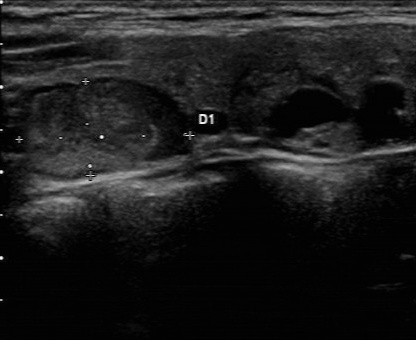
Thyroid sonogram, B-mode.
Calipers have been placed.
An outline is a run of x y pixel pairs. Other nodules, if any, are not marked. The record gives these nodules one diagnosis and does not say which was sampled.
Ultrasound: A lobed area that may be several touching nodules is marked at 416 47 277 33 232 82 228 111 182 112 175 97 209 75 188 53 162 63 152 82 102 73 25 87 17 98 20 173 69 183 173 169 192 157 199 135 226 131 244 152 326 158 416 145.
Diagnosis: benign, recorded for the image as a whole.